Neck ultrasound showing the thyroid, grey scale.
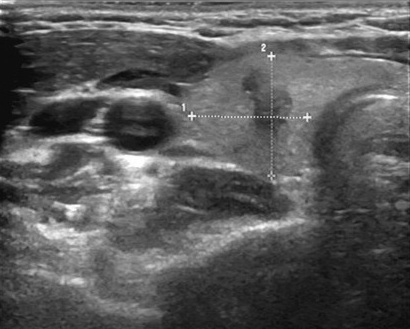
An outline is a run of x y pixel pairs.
The nodule is at 254 65 248 76 240 85 245 95 252 100 252 118 256 132 267 137 281 131 292 103 289 88 263 77. Cytology from needle biopsy was malignant.